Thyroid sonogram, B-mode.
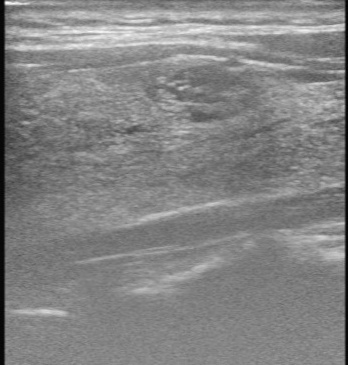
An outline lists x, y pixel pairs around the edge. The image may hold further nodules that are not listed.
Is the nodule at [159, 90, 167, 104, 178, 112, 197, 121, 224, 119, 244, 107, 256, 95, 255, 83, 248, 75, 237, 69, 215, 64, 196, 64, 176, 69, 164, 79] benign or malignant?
Needle biopsy: benign.